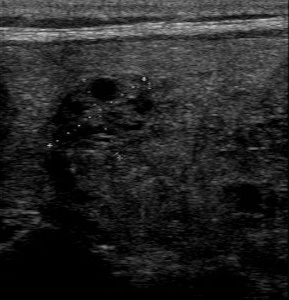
Grey-scale thyroid ultrasound image.
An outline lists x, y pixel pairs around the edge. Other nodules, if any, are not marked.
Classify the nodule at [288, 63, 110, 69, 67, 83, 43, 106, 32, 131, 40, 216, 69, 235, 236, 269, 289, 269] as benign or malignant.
Benign.